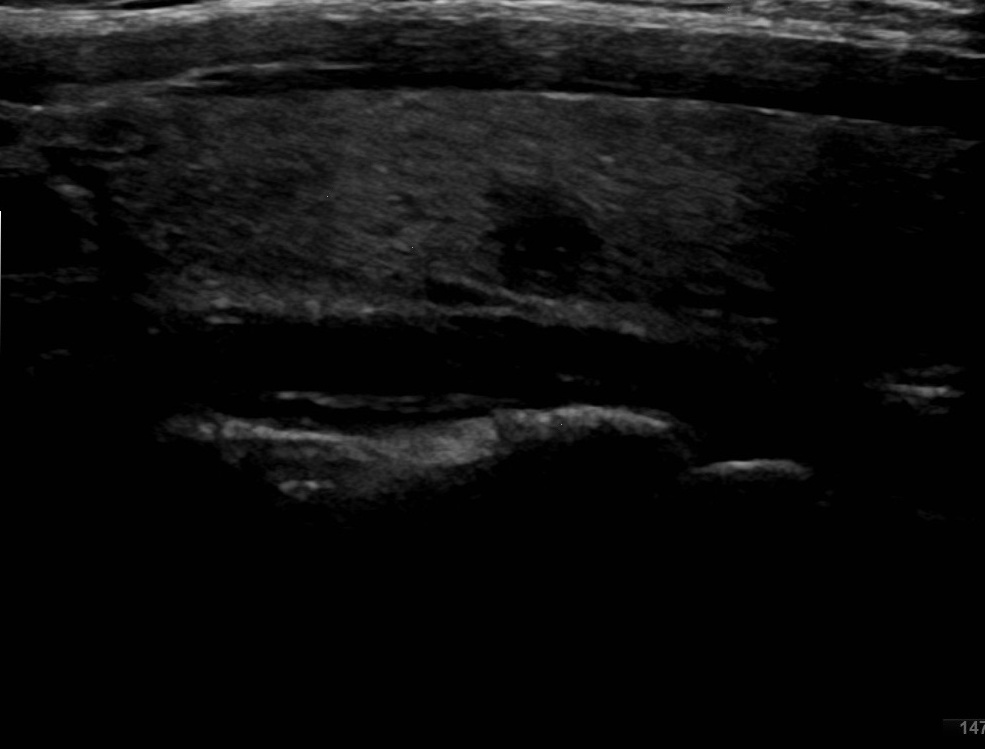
Still image from a thyroid ultrasound examination.
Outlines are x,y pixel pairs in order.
Malignant nodule (needle biopsy): [481,178,481,201,486,207,499,276,513,294,536,302,566,302,583,297,597,287,606,254,606,240,571,198,553,185,518,171,494,171].